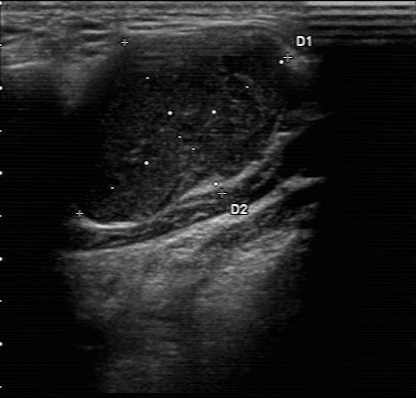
Thyroid sonogram, B-mode.
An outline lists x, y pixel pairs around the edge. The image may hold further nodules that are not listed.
{"nodules": [{"outline": [286, 41, 265, 29, 217, 26, 154, 36, 116, 50, 78, 96, 63, 146, 62, 169, 77, 217, 104, 231, 150, 226, 227, 195, 271, 164, 288, 146, 299, 117, 296, 63]}], "biopsy": "benign"}